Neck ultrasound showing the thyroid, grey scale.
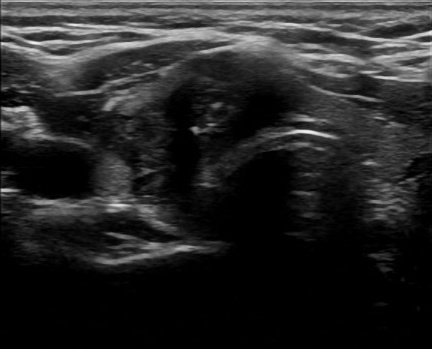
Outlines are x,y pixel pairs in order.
The nodule is at [273,62,229,53,128,88,105,105,105,147,146,210,188,238,213,240,215,191,224,162,244,139,300,110,304,102,301,87]. Cytology from needle biopsy was malignant.